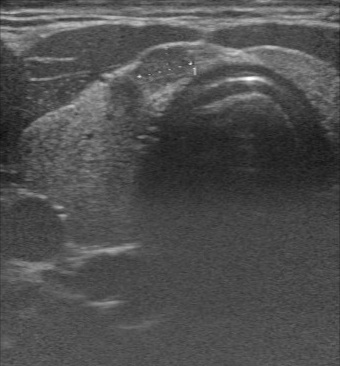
B-mode ultrasound of the thyroid.
Calipers have been placed.
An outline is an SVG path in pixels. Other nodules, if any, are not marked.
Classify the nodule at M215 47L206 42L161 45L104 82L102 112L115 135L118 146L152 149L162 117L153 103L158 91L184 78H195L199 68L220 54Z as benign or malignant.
Cytology from needle biopsy was malignant.